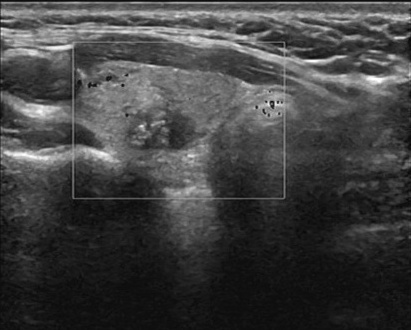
Still image from a thyroid ultrasound examination.
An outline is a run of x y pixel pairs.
nodule: 121 107 123 114 121 139 127 147 137 151 175 154 196 146 209 135 198 128 197 120 184 114 185 98 177 90 158 81 147 80 158 97 152 99 151 104 140 99 131 99
biopsy: malignant